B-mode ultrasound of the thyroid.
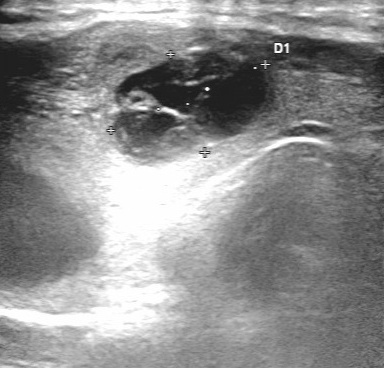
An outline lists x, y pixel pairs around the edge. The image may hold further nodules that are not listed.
{"nodules": [{"outline": [274, 74, 265, 61, 227, 44, 207, 44, 156, 55, 127, 70, 114, 83, 105, 113, 112, 144, 134, 157, 176, 157, 227, 144, 250, 133, 268, 113, 275, 93]}], "biopsy": "benign"}